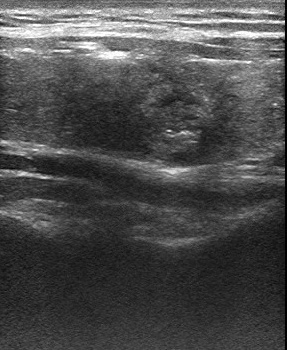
B-mode thyroid ultrasound.
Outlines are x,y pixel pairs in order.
Ultrasound: A focal thyroid nodule is seen at [146,80,132,101,133,113,142,134,159,148,178,155,203,155,223,147,233,137,241,121,242,102,238,87,229,76,212,70,187,67,160,73]. It spans about two fifths of the image width.
Biopsy: malignant.